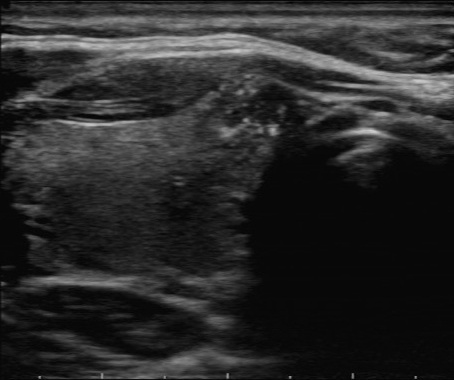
Grey-scale thyroid ultrasound image.
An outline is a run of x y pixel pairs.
Finding: A focal thyroid nodule is seen at 197 121 201 136 211 141 251 143 268 140 283 130 291 102 291 91 281 83 262 77 242 74 232 75 199 114. Its width is about a fifth of the image's.
Biopsy outcome: malignant.